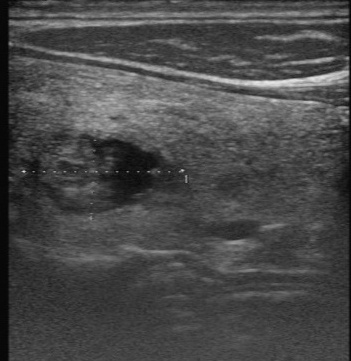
B-mode ultrasound of the thyroid.
The image carries calipers.
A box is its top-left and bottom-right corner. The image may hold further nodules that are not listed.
There is a thyroid nodule at (25, 132), (169, 212). Biopsy result: benign.